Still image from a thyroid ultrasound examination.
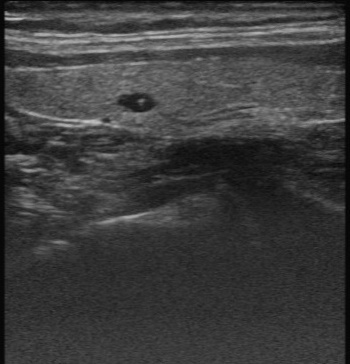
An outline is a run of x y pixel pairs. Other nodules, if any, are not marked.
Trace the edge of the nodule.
151 98 139 90 123 92 118 101 119 110 127 117 151 111
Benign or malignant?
Benign.